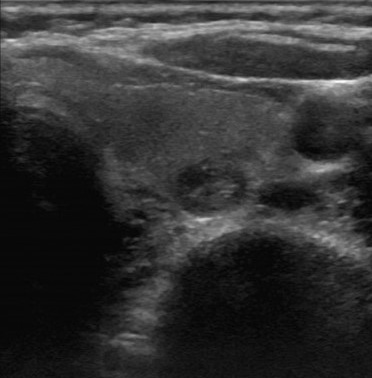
Grey-scale thyroid ultrasound image.
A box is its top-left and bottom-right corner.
Findings: A nodule is marked at (167, 156), (249, 220).
Cytology: benign.